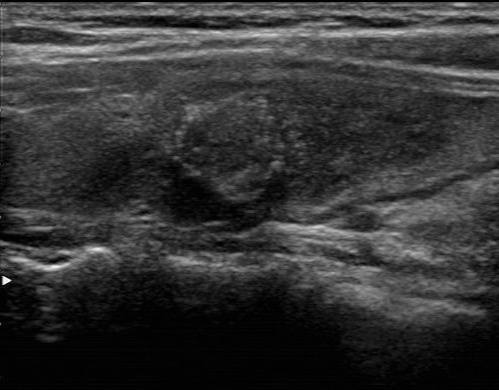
Grey-scale thyroid ultrasound image.
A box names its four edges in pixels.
There is a thyroid nodule at left=161, top=88, right=307, bottom=202. It was malignant on biopsy.